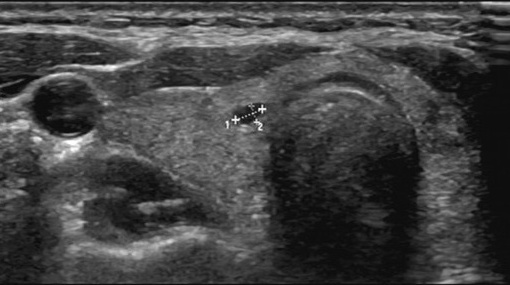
Neck ultrasound showing the thyroid, grey scale.
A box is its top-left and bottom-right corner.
A nodule is marked at (230, 102), (267, 128). It is recorded as malignant.